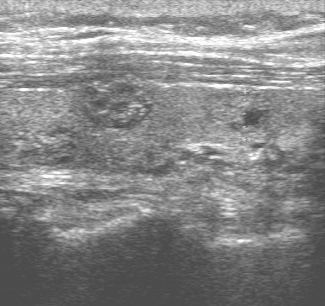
Still image from a thyroid ultrasound examination.
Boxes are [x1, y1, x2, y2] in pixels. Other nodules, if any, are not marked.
Biopsy-proven benign nodule at [88, 75, 152, 124].